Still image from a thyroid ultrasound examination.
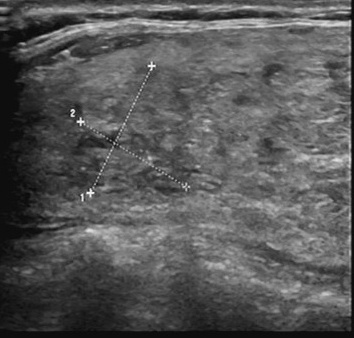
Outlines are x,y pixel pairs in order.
There is a thyroid nodule at [82,95,68,117,65,144,68,177,82,199,99,204,179,199,207,184,213,172,209,131,199,107,172,77,162,72,124,71,104,78]. Its width is about two fifths of the image's. It was benign on biopsy.